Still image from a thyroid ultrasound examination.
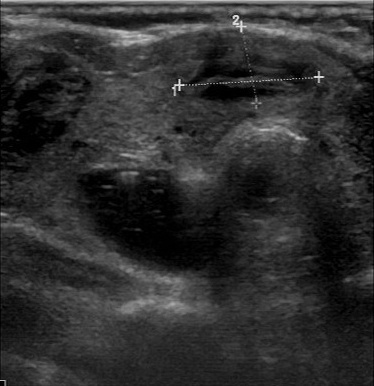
Calipers are visible.
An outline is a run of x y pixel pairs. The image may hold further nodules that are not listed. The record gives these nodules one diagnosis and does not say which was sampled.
Finding: Two nodules are marked, from left to right: 73 170 69 183 71 212 75 224 89 240 133 264 177 278 190 278 195 273 205 219 172 162 161 158 92 159; 192 91 198 97 212 102 237 104 287 103 310 90 322 77 322 68 318 63 306 59 292 48 269 39 233 32 210 34 206 37 194 57.
Diagnosis on record: benign, recorded for the image as a whole.